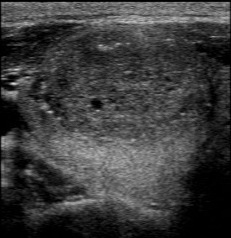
Still image from a thyroid ultrasound examination.
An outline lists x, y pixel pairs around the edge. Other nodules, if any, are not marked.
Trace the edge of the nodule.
[2, 71, 2, 91, 24, 108, 36, 136, 104, 153, 149, 154, 209, 128, 221, 105, 223, 74, 204, 31, 171, 23, 93, 21, 49, 40, 39, 57]
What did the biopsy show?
Cytology from needle biopsy was malignant.